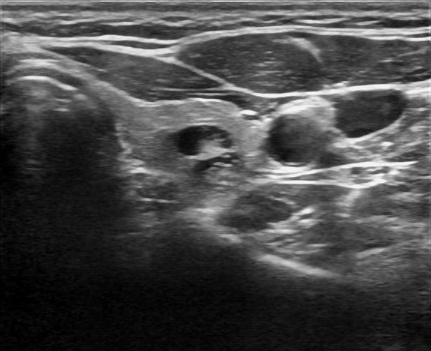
B-mode ultrasound of the thyroid.
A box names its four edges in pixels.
Malignant nodule (needle biopsy): left=175, top=123, right=254, bottom=187.